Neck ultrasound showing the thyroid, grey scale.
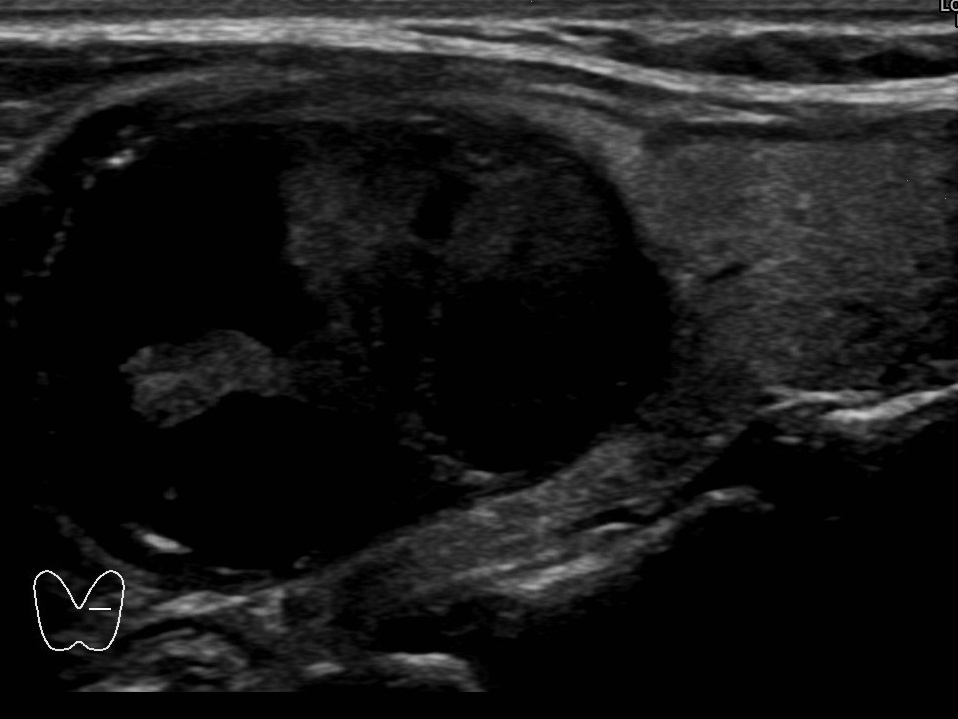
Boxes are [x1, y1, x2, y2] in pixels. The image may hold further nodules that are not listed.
Benign nodule (needle biopsy): [0, 73, 681, 607]. Its width is about three quarters of the image's.